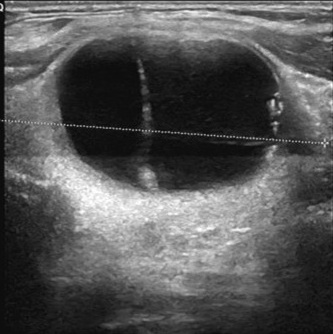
Still image from a thyroid ultrasound examination.
Calipers are visible.
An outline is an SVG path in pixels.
Biopsy-proven benign nodule at M273 69L246 43L194 38L91 42L56 67L58 124L75 156L90 169L130 185L215 190L254 176L274 150L280 94Z. Its width is about two thirds of the image's.